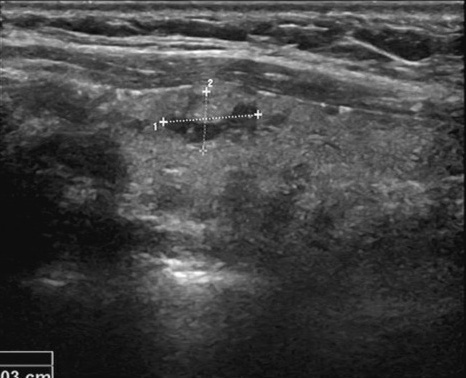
Still image from a thyroid ultrasound examination.
Calipers have been placed.
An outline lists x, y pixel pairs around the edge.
Location: [159, 109, 158, 123, 168, 136, 200, 150, 217, 149, 247, 139, 258, 131, 263, 117, 259, 103, 246, 92, 227, 87, 196, 84, 170, 90]
Cytology: benign